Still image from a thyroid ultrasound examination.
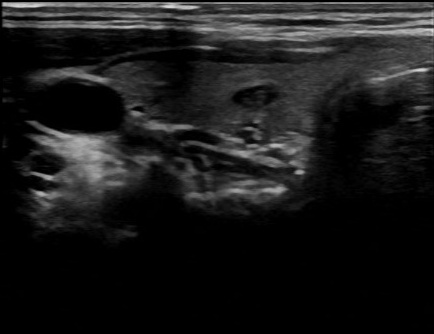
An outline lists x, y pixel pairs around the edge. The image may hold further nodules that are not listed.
{"nodules": [{"outline": [280, 88, 273, 84, 250, 85, 240, 88, 232, 95, 234, 105, 244, 110, 257, 109, 272, 105, 281, 98]}], "recorded_diagnosis": "benign"}